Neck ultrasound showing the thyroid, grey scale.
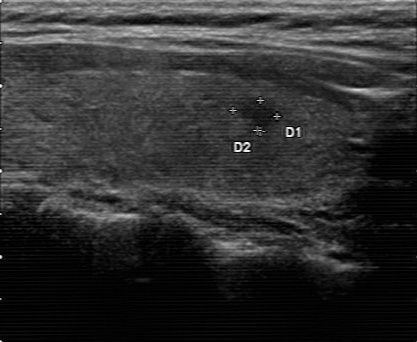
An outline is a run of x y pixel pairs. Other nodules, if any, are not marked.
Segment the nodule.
231 110 231 121 249 130 263 131 277 125 280 118 275 106 269 100 266 99 242 100 238 102
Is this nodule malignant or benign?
Recorded diagnosis: malignant.